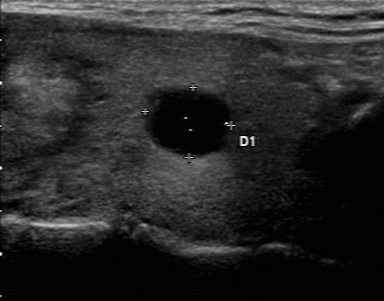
B-mode thyroid ultrasound.
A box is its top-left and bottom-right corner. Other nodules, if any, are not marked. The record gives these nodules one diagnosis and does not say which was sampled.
Findings: Two nodules are marked, from left to right: (1, 42), (113, 172); (145, 83), (231, 161).
Recorded diagnosis: benign, recorded for the image as a whole.